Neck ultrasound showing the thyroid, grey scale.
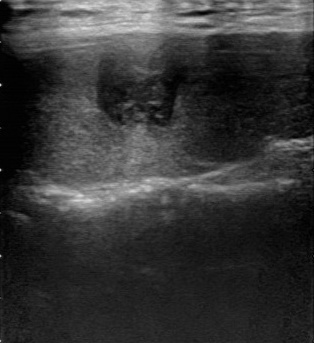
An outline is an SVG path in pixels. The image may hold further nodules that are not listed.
Biopsy-proven malignant nodule at M98 56L94 108L100 120L123 130L140 125L149 137L158 138L170 132L176 120V103L190 78L187 58L158 50L150 55V69L137 71L133 57L124 52L110 50Z. It spans about a third of the image width.